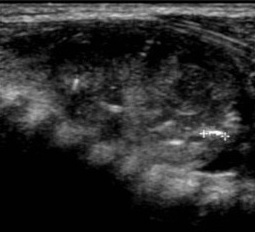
Grey-scale thyroid ultrasound image.
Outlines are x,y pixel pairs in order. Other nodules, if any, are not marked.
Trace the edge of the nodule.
[0,37,2,52,16,60,31,88,72,134,144,163,179,168,191,161,201,166,231,143,241,126,246,90,237,57,205,35,157,22,91,18,33,24]
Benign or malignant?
Biopsy result: malignant.